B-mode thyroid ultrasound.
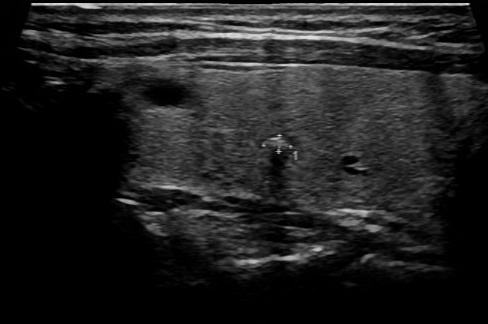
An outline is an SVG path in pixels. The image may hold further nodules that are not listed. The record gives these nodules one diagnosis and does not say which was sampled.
Ultrasound: There are three marked nodules (left to right): M137 92L139 105L149 110L170 112L187 108L193 104L199 96L191 86L173 77L152 76L143 80Z; M262 145V150L272 157L286 158L293 155L299 148L298 135H273L264 140Z; M339 157L338 164L346 174H363L370 171L367 157L355 150L342 154Z.
Diagnosis: benign, recorded for the image as a whole.